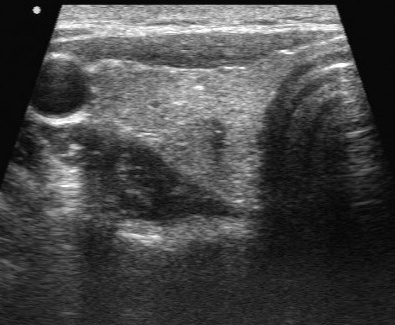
Thyroid sonogram, B-mode.
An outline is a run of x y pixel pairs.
Nodule: 209 113 201 119 197 128 197 145 203 162 211 166 220 166 226 150 228 125 224 118
Biopsy result: malignant